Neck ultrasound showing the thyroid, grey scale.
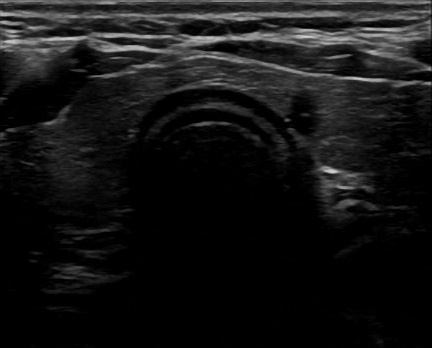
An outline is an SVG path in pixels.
Nodule: M303 90L295 93L292 96L286 110V123L287 127L296 134L306 138H313L318 135L323 125L324 108L322 99L319 95L312 91Z
Recorded diagnosis: malignant